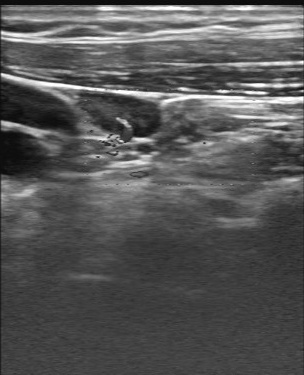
Neck ultrasound showing the thyroid, grey scale.
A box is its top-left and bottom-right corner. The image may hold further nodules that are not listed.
Findings: Thyroid nodule: (66, 88), (164, 140).
Cytology: benign.